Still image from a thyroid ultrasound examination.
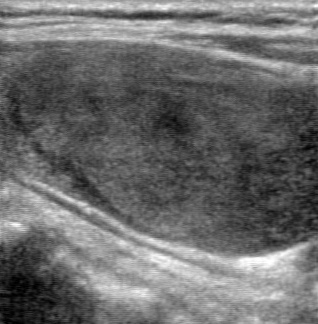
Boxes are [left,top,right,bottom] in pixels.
Nodule: [4,49,318,263]
Biopsy result: benign